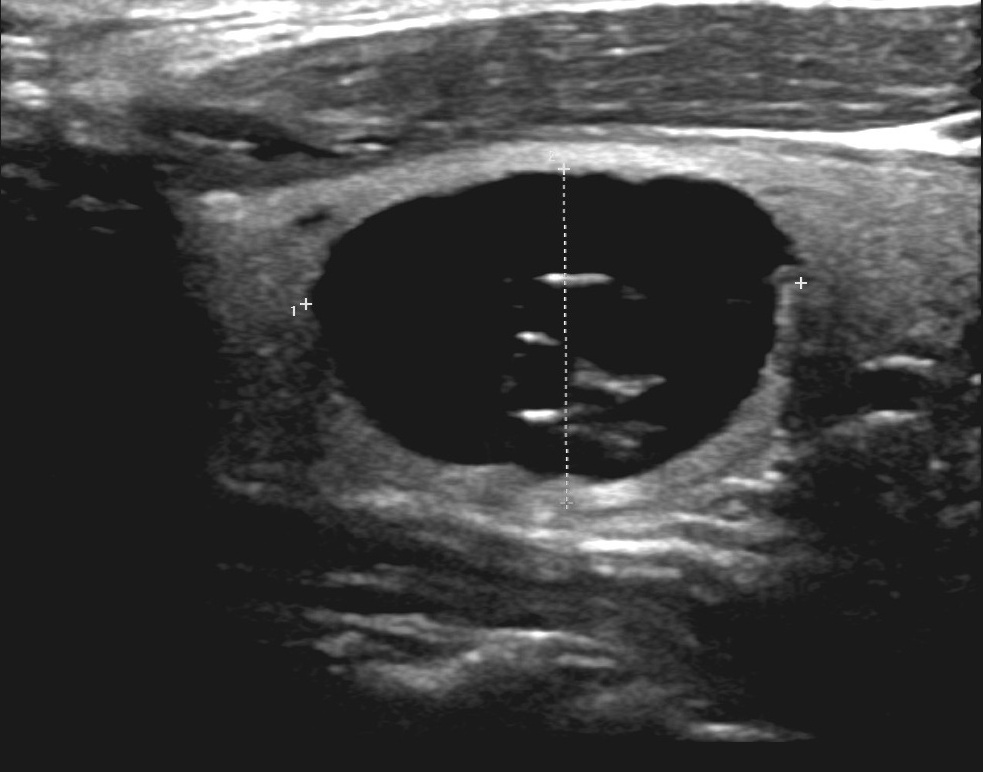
Neck ultrasound showing the thyroid, grey scale.
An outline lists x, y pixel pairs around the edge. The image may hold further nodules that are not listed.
{"nodules": [{"outline": [308, 278, 321, 349, 348, 408, 379, 440, 427, 465, 511, 484, 622, 485, 736, 434, 767, 397, 789, 345, 797, 247, 755, 193, 716, 177, 516, 172, 357, 217]}], "biopsy": "benign"}